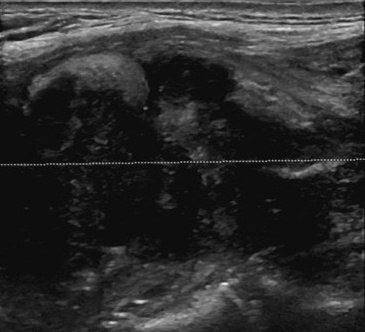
Grey-scale thyroid ultrasound image.
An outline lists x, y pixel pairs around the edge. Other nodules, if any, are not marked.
{"nodules": [{"outline": [5, 90, 4, 285, 64, 312, 86, 309, 119, 279, 180, 266, 365, 288, 365, 122, 187, 44, 35, 58]}], "biopsy": "malignant"}